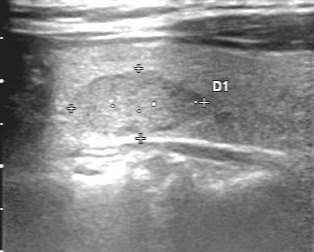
B-mode thyroid ultrasound.
Calipers have been placed.
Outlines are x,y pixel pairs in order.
A nodule is marked at [68,107,74,121,106,136,136,137,172,132,186,124,197,112,197,96,170,79,150,72,98,74,84,83,72,95]. It spans about two fifths of the image width. Benign on needle biopsy.